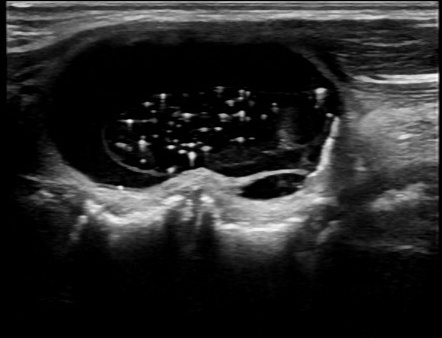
Neck ultrasound showing the thyroid, grey scale.
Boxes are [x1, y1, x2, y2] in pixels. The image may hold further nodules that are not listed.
{"nodules": [{"box": [45, 30, 343, 189]}], "biopsy": "benign"}